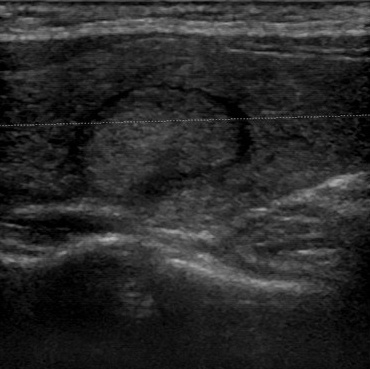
Thyroid sonogram, B-mode.
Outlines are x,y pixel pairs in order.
Nodule: [236,109,204,87,177,80,137,85,101,100,75,140,68,163,81,182,107,195,135,198,183,177,210,174,234,159,241,132]
Biopsy result: benign